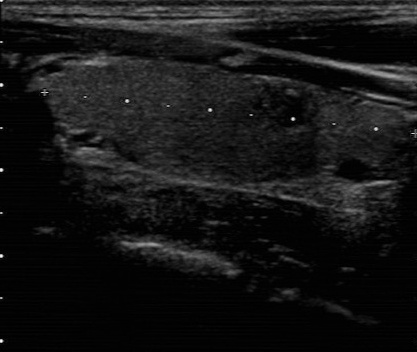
Neck ultrasound showing the thyroid, grey scale.
Calipers have been placed.
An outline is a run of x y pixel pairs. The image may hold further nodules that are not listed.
A focal thyroid nodule is seen at 255 91 253 103 259 117 268 123 293 128 303 125 309 115 310 102 306 93 271 85 267 85. Biopsy result: malignant.